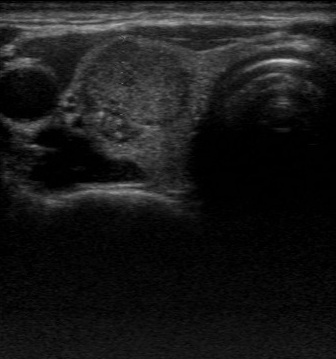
B-mode ultrasound of the thyroid.
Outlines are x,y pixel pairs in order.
Malignant nodule (needle biopsy): [125,38,98,50,82,70,62,106,73,114,69,123,72,127,82,128,118,144,135,144,172,127,186,116,195,72,186,62,168,53].